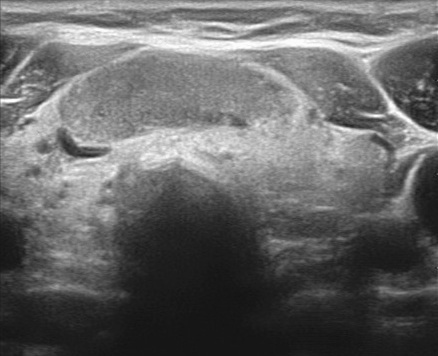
B-mode ultrasound of the thyroid.
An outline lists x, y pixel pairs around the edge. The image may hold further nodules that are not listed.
{"nodules": [{"outline": [63, 124, 72, 134, 100, 144, 174, 128, 223, 127, 285, 136, 301, 109, 271, 80, 253, 71, 207, 58, 162, 55, 129, 60, 83, 81, 66, 104]}], "biopsy": "benign"}